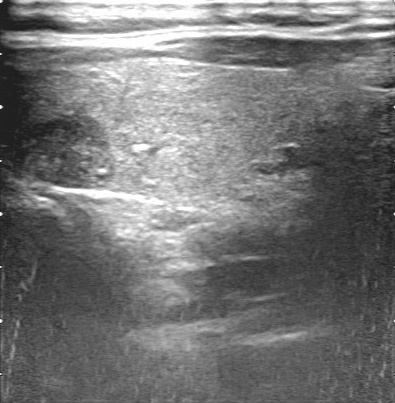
Still image from a thyroid ultrasound examination.
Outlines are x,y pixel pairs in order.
The nodule is at [120,160,111,148,112,139,104,123,86,111,86,103,76,100,50,113,48,119,19,124,0,151,3,178,18,182,31,195,44,196,52,186,77,190,106,189,117,175]. Needle biopsy: malignant.